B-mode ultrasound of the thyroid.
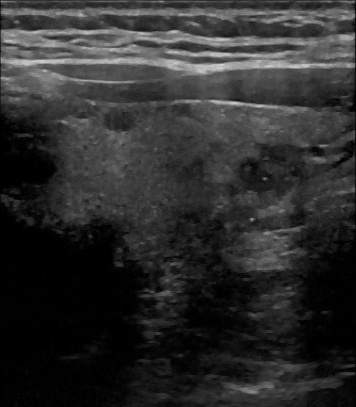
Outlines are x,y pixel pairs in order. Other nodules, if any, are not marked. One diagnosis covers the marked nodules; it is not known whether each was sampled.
Two nodules are marked, from left to right: [104,111,102,118,103,128,112,130,120,134,132,130,135,123,132,111,121,106,112,106]; [356,143,351,140,330,146,301,148,254,141,252,146,258,150,254,154,241,157,234,171,239,189,271,195,279,202,308,182,355,156]. One diagnosis is recorded for this image: benign.